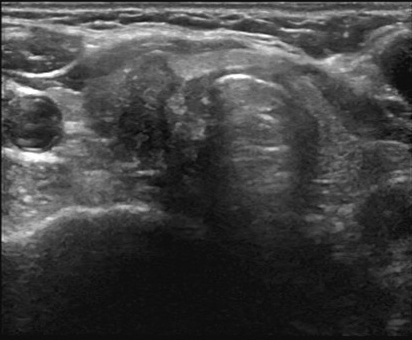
B-mode thyroid ultrasound.
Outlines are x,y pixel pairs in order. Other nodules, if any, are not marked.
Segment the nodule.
[157,49,137,53,114,73,87,80,81,90,85,124,106,148,117,174,115,180,134,201,147,205,157,202,160,194,193,179,207,148,211,113,198,111,188,104,187,79,171,66,170,52]
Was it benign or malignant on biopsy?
Malignant.